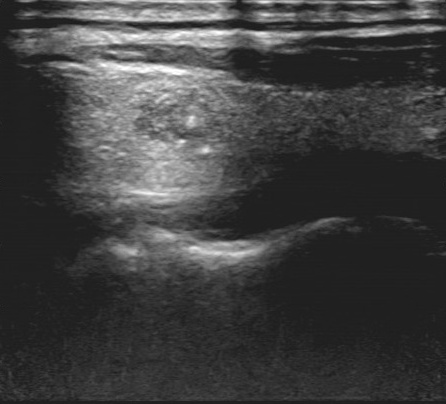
Neck ultrasound showing the thyroid, grey scale.
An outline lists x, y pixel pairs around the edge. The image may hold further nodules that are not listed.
{"nodules": [{"outline": [131, 125, 133, 134, 153, 143, 176, 149, 208, 149, 224, 140, 222, 124, 208, 94, 194, 86, 161, 85, 152, 90, 137, 107]}], "biopsy": "malignant"}